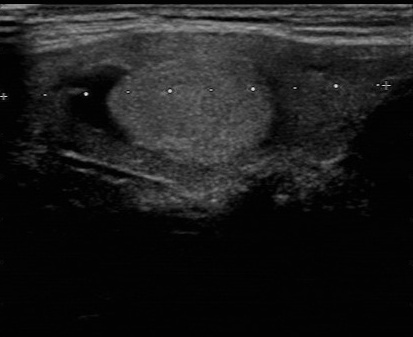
Thyroid sonogram, B-mode.
The image carries calipers.
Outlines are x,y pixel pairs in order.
There is a thyroid nodule at [289,101,285,86,259,60,238,55,172,56,127,70,96,61,90,69,62,67,50,83,50,89,62,94,58,129,66,137,98,133,107,142,131,144,173,164,207,172,275,143,287,130]. Benign on needle biopsy.